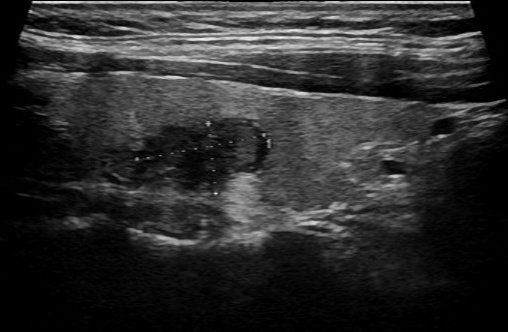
Still image from a thyroid ultrasound examination.
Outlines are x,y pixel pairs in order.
Biopsy-proven malignant nodule at [267,131,259,124,245,120,172,123,152,129,128,146,126,159,134,170,156,185,216,194,240,186,260,175,267,154].